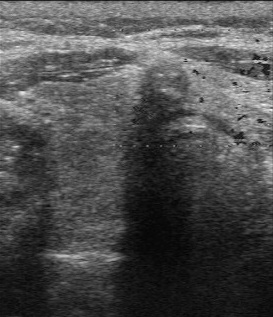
Ultrasound image of the thyroid gland.
Calipers are visible.
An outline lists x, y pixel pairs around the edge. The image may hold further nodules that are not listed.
nodule: [161, 58, 149, 67, 143, 80, 141, 92, 147, 102, 164, 111, 175, 112, 183, 108, 190, 92, 189, 72, 187, 65, 184, 61, 173, 58]
biopsy: benign